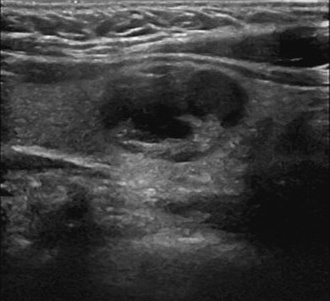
B-mode ultrasound of the thyroid.
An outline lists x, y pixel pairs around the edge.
A focal thyroid nodule is seen at [106, 84, 99, 104, 102, 127, 119, 145, 141, 156, 187, 164, 210, 160, 227, 152, 244, 130, 246, 90, 241, 79, 228, 71, 201, 65, 149, 64, 129, 68]. Cytology from needle biopsy was benign.